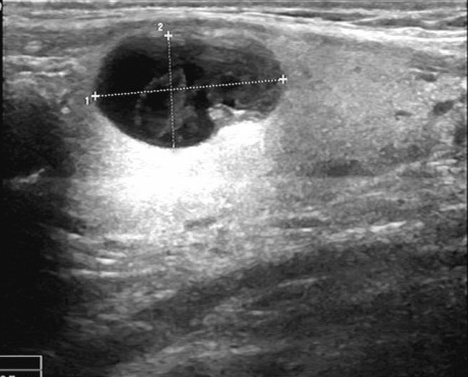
Thyroid sonogram, B-mode.
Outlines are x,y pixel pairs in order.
There is a thyroid nodule at [93,72,92,99,107,123,134,141,166,150,207,145,222,128,234,122,267,119,279,108,288,84,285,64,270,45,252,36,148,31,122,36,105,47]. Biopsy result: benign.